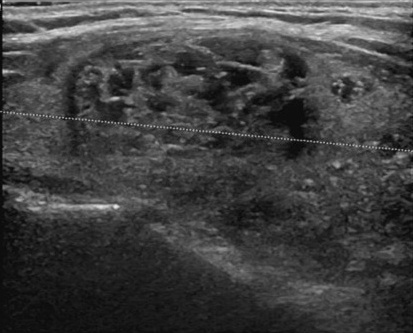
Thyroid sonogram, B-mode.
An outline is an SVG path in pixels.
Nodule: M64 82L68 141L81 157L96 161L278 167L314 159L326 138L312 88L315 65L265 38L154 33L92 48L72 61Z
Biopsy result: malignant